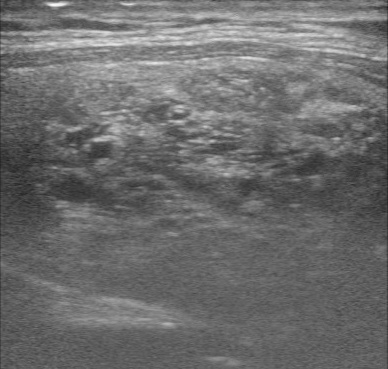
Neck ultrasound showing the thyroid, grey scale.
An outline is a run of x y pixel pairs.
Thyroid nodule: 370 115 345 85 257 67 165 65 59 106 36 165 50 204 60 210 163 228 245 226 317 201 348 179 373 134. It was benign on biopsy.